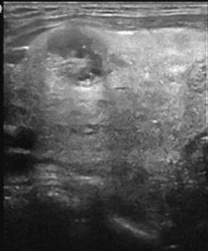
Still image from a thyroid ultrasound examination.
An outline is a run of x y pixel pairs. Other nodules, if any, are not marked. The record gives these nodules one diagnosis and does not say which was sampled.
Location: 44 40 46 62 53 76 80 88 95 86 105 81 115 70 132 66 138 59 137 51 131 48 120 48 113 52 101 35 80 26 61 27 50 32 (lobed; may hold touching nodules)
Diagnosis: benign (for the image as a whole)